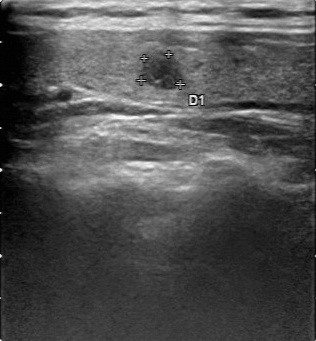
B-mode ultrasound of the thyroid.
Calipers have been placed.
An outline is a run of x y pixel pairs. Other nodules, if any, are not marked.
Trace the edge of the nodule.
146 50 136 69 137 79 153 89 164 92 180 91 185 87 186 80 183 63 178 55 174 53 170 48 162 46 152 47
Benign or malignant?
Biopsy result: malignant.